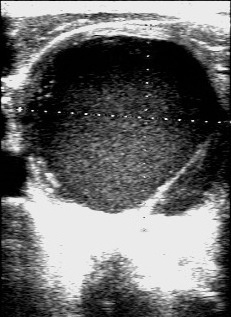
B-mode thyroid ultrasound.
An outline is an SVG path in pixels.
The nodule is at M42 55L13 110L20 157L33 183L85 207L132 216L172 215L210 194L231 140V101L213 62L198 45L165 28L125 25L82 32Z. Cytology from needle biopsy was benign.